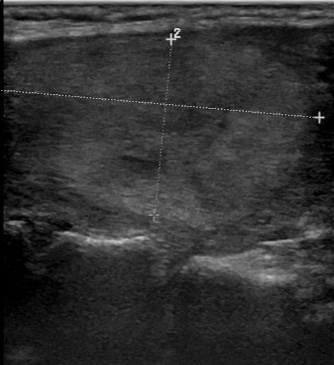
Still image from a thyroid ultrasound examination.
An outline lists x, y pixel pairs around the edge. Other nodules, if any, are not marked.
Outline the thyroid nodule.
[306, 81, 287, 59, 210, 37, 19, 51, 1, 70, 0, 153, 34, 181, 93, 207, 189, 223, 230, 222, 298, 156]
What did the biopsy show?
It was benign on biopsy.